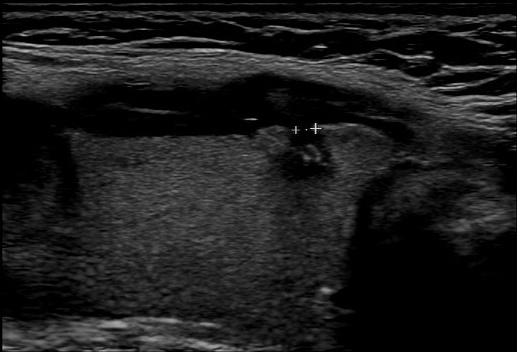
Grey-scale thyroid ultrasound image.
The image carries calipers.
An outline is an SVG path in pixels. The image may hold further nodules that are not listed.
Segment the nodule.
M320 126L303 125L296 126L288 130L282 142L279 159L282 170L292 179L302 181L316 179L329 169L333 158V140L329 131Z
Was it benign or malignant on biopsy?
Biopsy result: malignant.